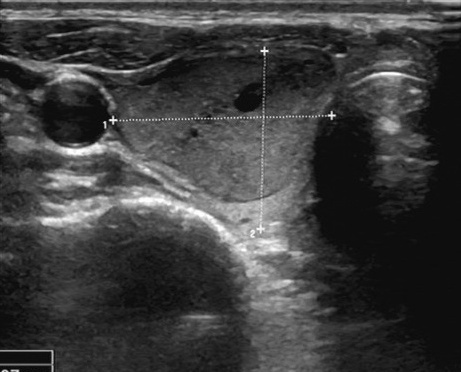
Neck ultrasound showing the thyroid, grey scale.
Calipers are visible.
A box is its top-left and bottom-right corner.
A nodule is marked at (118, 48), (329, 198). Biopsy result: benign.